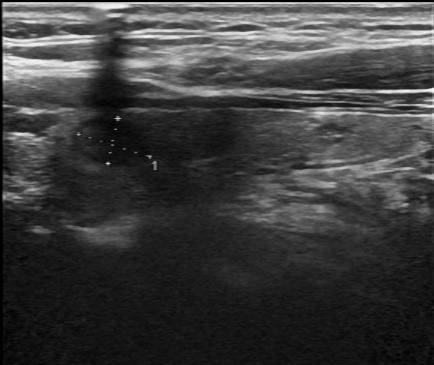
B-mode ultrasound of the thyroid.
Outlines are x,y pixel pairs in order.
There is a thyroid nodule at [72,130,72,141,75,147,85,158,93,162,113,165,131,165,149,158,151,151,150,137,145,127,134,118,116,114,96,114,85,119]. Needle biopsy: benign.